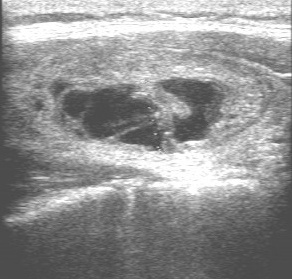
Thyroid sonogram, B-mode.
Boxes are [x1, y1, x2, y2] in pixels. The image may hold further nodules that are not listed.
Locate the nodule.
[47, 46, 271, 152]
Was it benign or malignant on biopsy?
Benign.